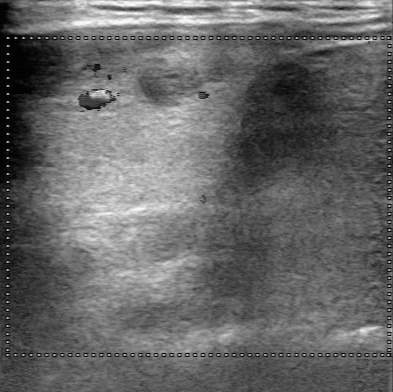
Still image from a thyroid ultrasound examination.
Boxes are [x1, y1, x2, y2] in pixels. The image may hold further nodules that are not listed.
A focal thyroid nodule is seen at [133, 48, 206, 105]. Benign on needle biopsy.